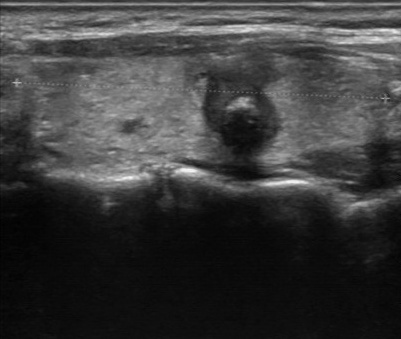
Neck ultrasound showing the thyroid, grey scale.
Calipers are visible.
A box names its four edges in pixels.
The nodule is at left=192, top=53, right=286, bottom=153. It was malignant on biopsy.